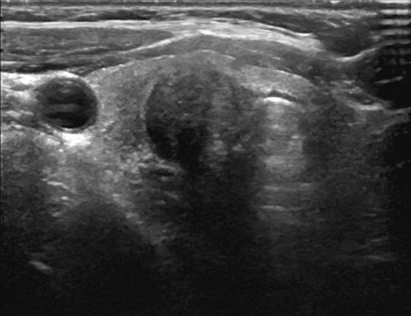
B-mode ultrasound of the thyroid.
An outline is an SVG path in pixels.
A nodule is marked at M177 65L146 92L142 108V132L146 144L161 162L178 167L197 169L224 163L232 155L236 134L252 96L237 80L195 64Z. Biopsy result: malignant.